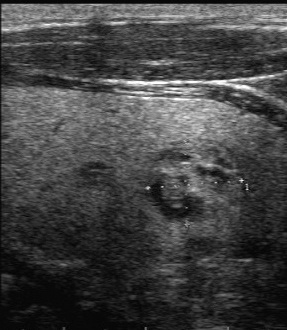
Still image from a thyroid ultrasound examination.
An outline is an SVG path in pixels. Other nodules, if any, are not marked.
Ultrasound: The nodule is at M158 150L147 180L151 196L161 211L172 217L197 220L214 217L234 207L242 188L241 169L237 157L225 145L190 140L178 141Z.
Biopsy: benign.